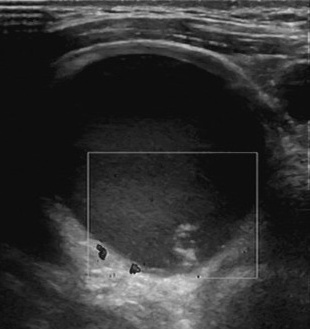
Ultrasound image of the thyroid gland.
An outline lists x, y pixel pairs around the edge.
Benign nodule (needle biopsy): [63, 70, 49, 79, 51, 192, 123, 265, 177, 274, 225, 252, 272, 168, 278, 135, 266, 100, 210, 68, 160, 51, 116, 52].